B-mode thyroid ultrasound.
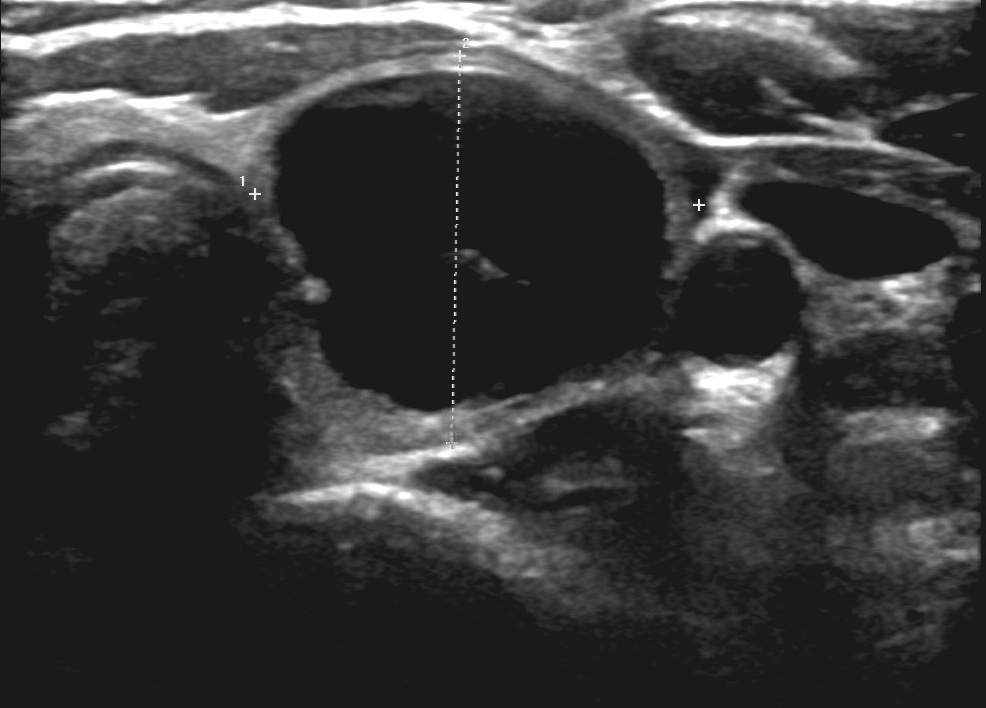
The image carries calipers.
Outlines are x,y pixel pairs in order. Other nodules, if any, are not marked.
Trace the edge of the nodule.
[535,56,486,47,384,62,292,99,271,121,259,187,278,283,342,392,422,436,577,404,650,344,674,294,693,219,683,177,636,112]
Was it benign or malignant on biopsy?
Benign.